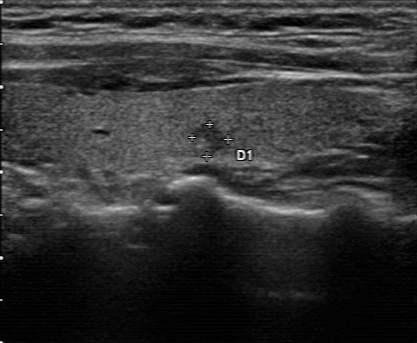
B-mode thyroid ultrasound.
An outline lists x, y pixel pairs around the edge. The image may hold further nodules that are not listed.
{"nodules": [{"outline": [210, 118, 202, 120, 191, 129, 187, 138, 187, 151, 196, 158, 210, 158, 233, 149, 231, 138, 226, 131]}], "recorded_diagnosis": "malignant"}